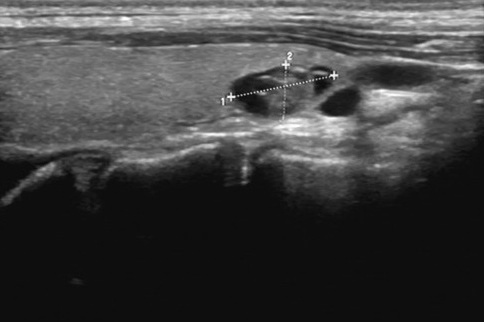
Still image from a thyroid ultrasound examination.
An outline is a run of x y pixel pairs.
A nodule is marked at 227 91 239 107 276 117 304 114 349 117 360 108 366 96 323 65 277 62 243 71 231 77. Benign on needle biopsy.